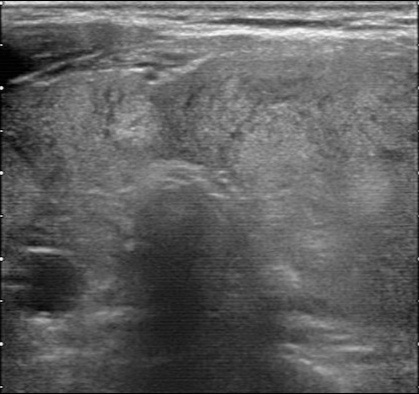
B-mode ultrasound of the thyroid.
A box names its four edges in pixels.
Findings: A focal thyroid nodule is seen at left=104, top=64, right=418, bottom=209. Its width is about three quarters of the image's.
Cytology: benign.